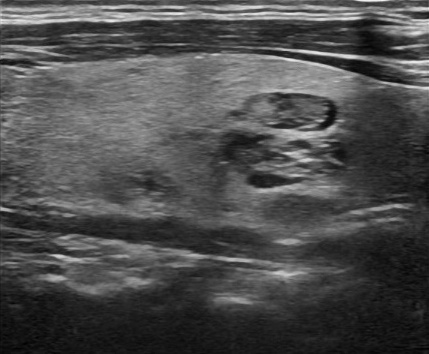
Still image from a thyroid ultrasound examination.
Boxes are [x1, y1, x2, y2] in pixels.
nodule: [222, 90, 348, 191]
biopsy: benign